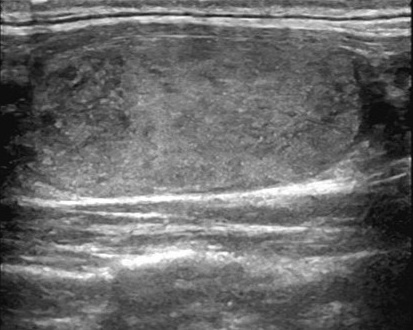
Neck ultrasound showing the thyroid, grey scale.
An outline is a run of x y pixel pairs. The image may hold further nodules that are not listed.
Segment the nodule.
15 169 37 198 222 195 333 180 362 126 351 51 330 37 115 34 39 52 35 102 51 110 55 124 27 132 21 141 38 152
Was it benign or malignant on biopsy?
Benign.